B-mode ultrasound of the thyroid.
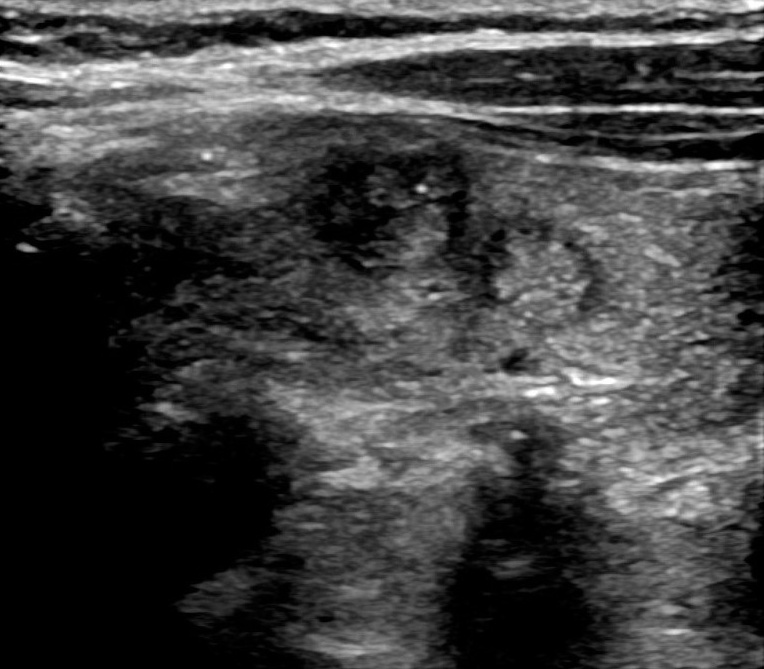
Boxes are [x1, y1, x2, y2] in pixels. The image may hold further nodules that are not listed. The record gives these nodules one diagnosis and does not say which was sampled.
{"nodules": [{"box": [295, 122, 471, 281]}, {"box": [476, 228, 598, 323]}], "recorded_diagnosis": "malignant"}